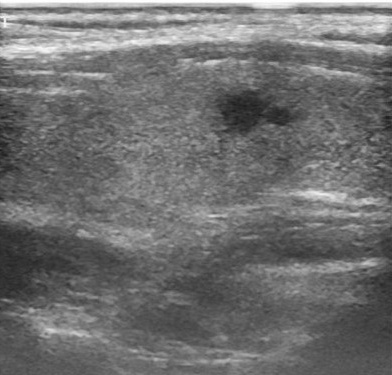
Still image from a thyroid ultrasound examination.
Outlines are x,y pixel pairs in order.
Benign nodule (needle biopsy): [214,99,220,111,222,124,232,135,238,138,250,134,259,120,278,127,290,123,291,114,287,105,276,105,274,103,275,94,266,93,260,88,249,87,241,90,218,91].